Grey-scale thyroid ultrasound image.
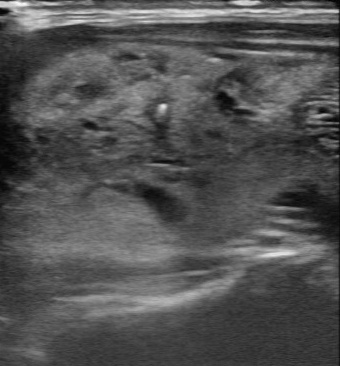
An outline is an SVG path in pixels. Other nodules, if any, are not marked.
The nodule is at M29 122L35 156L67 183L85 190L174 189L244 161L261 133L263 102L252 75L221 51L124 41L93 48L57 70L42 88Z. Biopsy result: benign.